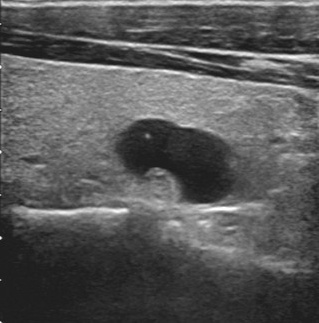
Grey-scale thyroid ultrasound image.
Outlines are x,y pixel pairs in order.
There is a thyroid nodule at [113,138,113,152,123,171,138,184,149,180,162,181,170,202,182,206,214,205,233,196,241,173,248,172,253,162,233,149,227,139,192,125,182,126,167,118,139,118,119,129]. Cytology from needle biopsy was benign.